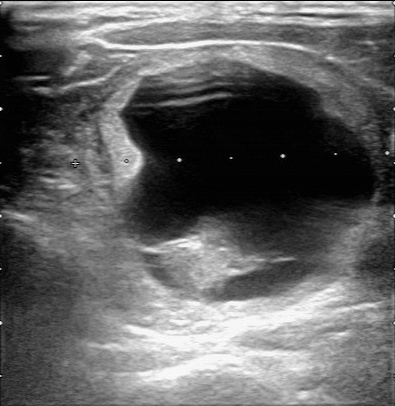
Grey-scale thyroid ultrasound image.
The image carries calipers.
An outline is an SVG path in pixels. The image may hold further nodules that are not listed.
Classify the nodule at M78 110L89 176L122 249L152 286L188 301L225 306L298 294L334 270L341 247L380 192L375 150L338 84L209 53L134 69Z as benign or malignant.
Malignant.